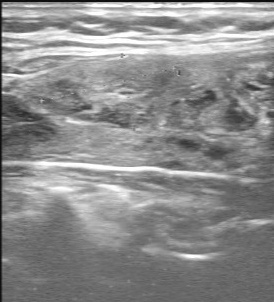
Grey-scale thyroid ultrasound image.
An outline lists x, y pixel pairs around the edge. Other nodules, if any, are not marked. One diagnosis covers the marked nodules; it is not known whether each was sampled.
One lobed outline is marked, which may hold touching nodules: [274, 139, 274, 64, 225, 67, 219, 77, 197, 76, 185, 66, 102, 65, 26, 91, 33, 104, 91, 125, 213, 129, 230, 137]. The diagnosis recorded for this image is benign.